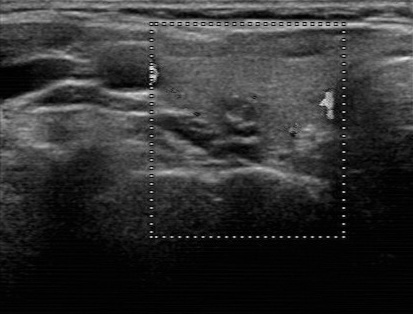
Ultrasound image of the thyroid gland.
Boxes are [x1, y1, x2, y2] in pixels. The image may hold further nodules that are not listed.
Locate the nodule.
[223, 98, 257, 129]
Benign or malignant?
Recorded diagnosis: benign.